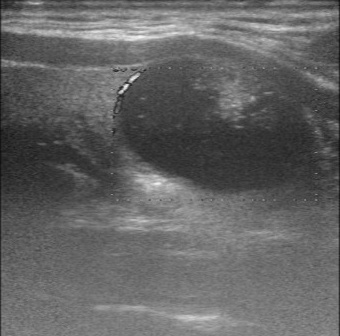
Still image from a thyroid ultrasound examination.
The image carries calipers.
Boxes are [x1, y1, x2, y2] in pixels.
Nodule: [115, 56, 322, 198]
Biopsy result: benign